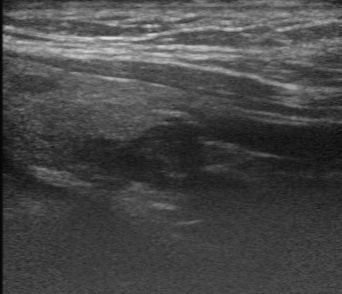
Grey-scale thyroid ultrasound image.
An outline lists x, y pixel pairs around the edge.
A focal thyroid nodule is seen at [200, 133, 193, 127, 181, 123, 161, 124, 148, 129, 129, 144, 129, 167, 142, 183, 158, 185, 186, 184, 196, 176, 204, 157, 204, 141]. It spans about a fifth of the image width. Benign on needle biopsy.